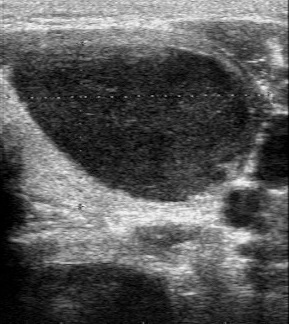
B-mode thyroid ultrasound.
Calipers have been placed.
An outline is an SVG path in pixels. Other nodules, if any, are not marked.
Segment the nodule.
M2 72L38 132L72 169L103 191L146 204H184L221 188L267 126L273 109L266 91L226 47L193 39H61L14 50Z
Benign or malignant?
Benign on needle biopsy.